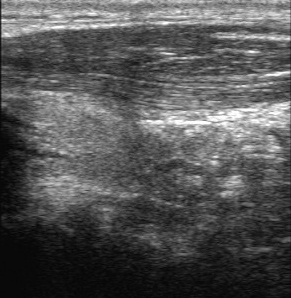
Still image from a thyroid ultrasound examination.
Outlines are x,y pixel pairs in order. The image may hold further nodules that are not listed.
Biopsy-proven benign nodule at [129,137,139,175,167,199,212,206,260,200,275,189,283,164,284,147,280,135,263,124,142,122,136,125]. It spans about half of the image width.